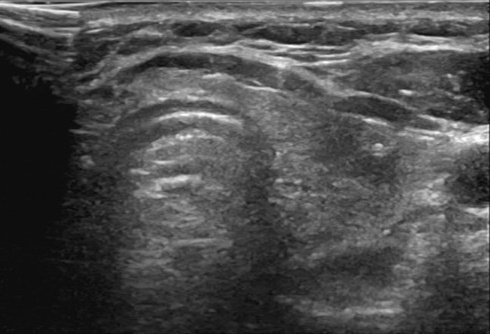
Neck ultrasound showing the thyroid, grey scale.
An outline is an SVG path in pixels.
Findings: The nodule is at M313 118L309 135L313 159L336 177L363 190L383 196L399 192L402 182L397 175L401 162L402 143L398 134L375 122H360L324 110Z. Its width is about a fifth of the image's.
Cytology: malignant.